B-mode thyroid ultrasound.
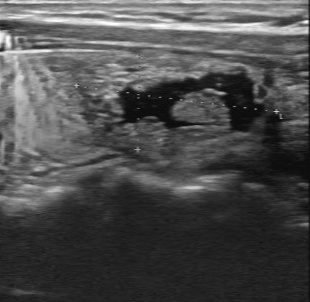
Calipers have been placed.
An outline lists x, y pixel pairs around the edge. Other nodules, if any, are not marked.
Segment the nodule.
[75, 83, 81, 111, 95, 136, 112, 146, 141, 153, 200, 155, 243, 141, 276, 114, 276, 88, 269, 78, 229, 63, 174, 56, 114, 56, 88, 68]
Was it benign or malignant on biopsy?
Benign.